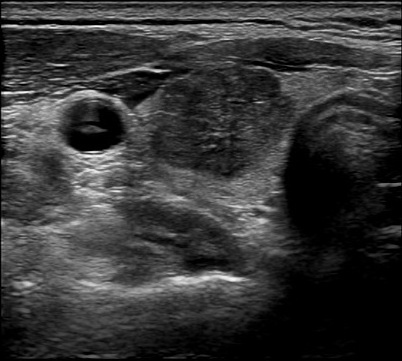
B-mode ultrasound of the thyroid.
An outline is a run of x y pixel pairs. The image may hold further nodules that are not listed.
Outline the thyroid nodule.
272 71 223 63 162 87 154 96 151 109 153 148 162 159 186 172 221 181 239 179 258 170 279 144 289 116 286 86
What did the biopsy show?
It was malignant on biopsy.